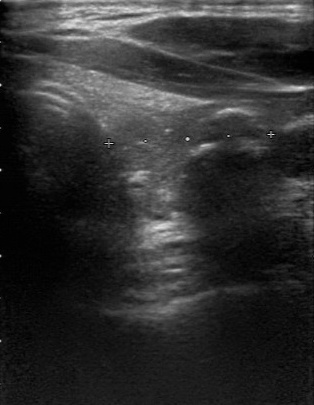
Still image from a thyroid ultrasound examination.
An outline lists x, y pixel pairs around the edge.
Ultrasound: A nodule is marked at [258, 107, 241, 100, 220, 100, 164, 111, 136, 101, 126, 102, 108, 116, 102, 132, 112, 160, 124, 174, 123, 202, 141, 217, 168, 216, 179, 205, 186, 185, 193, 178, 253, 167, 268, 159, 275, 148, 275, 137]. Its width is about three fifths of the image's.
Biopsy: malignant.